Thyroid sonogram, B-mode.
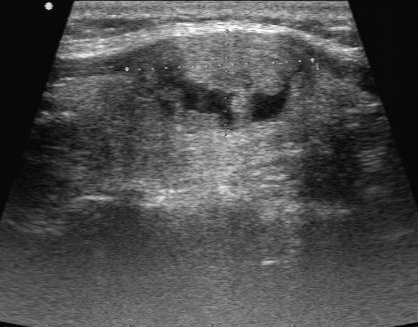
Calipers have been placed.
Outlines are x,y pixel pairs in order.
Thyroid nodule: [314,58,298,45,271,38,182,40,146,51,124,66,124,74,150,108,189,130,228,131,287,113,296,74,311,65]. Benign on needle biopsy.